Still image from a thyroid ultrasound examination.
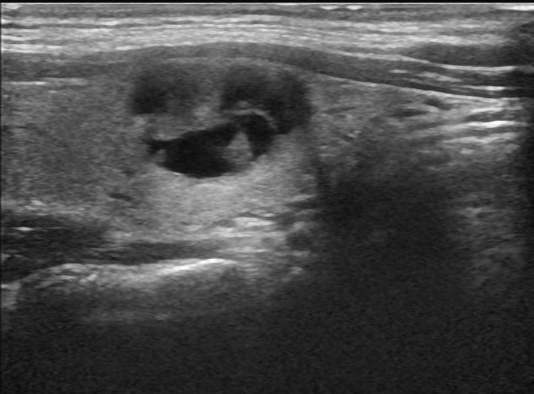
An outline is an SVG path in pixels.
Finding: Thyroid nodule: M121 105L124 128L136 144L143 164L155 170L213 180L262 160L276 147L280 137L308 125L314 107L310 89L291 75L249 62L144 66Z.
Biopsy outcome: benign.